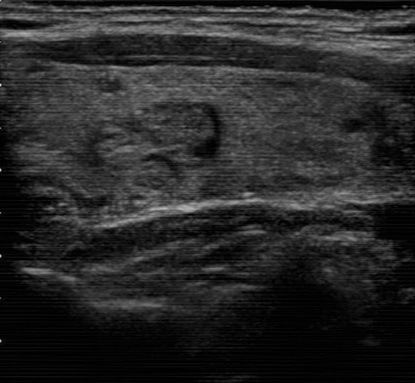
Still image from a thyroid ultrasound examination.
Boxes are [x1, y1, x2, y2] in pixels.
Finding: A focal thyroid nodule is seen at [44, 97, 239, 224].
Biopsy outcome: malignant.